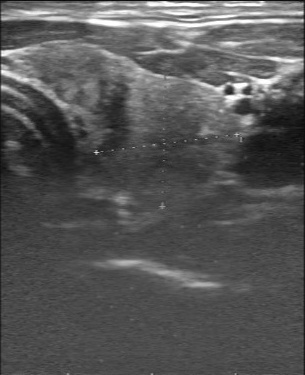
Neck ultrasound showing the thyroid, grey scale.
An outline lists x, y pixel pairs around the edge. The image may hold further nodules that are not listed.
{"nodules": [{"outline": [34, 49, 31, 52, 32, 70, 59, 105, 67, 132, 81, 155, 99, 162, 111, 161, 122, 155, 130, 140, 128, 108, 131, 95, 126, 85, 106, 70, 102, 57, 88, 50, 68, 50, 53, 46]}], "biopsy": "malignant"}